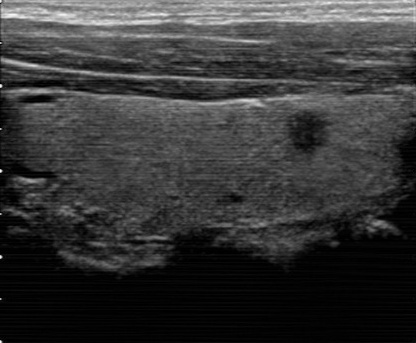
B-mode thyroid ultrasound.
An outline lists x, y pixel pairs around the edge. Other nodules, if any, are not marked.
Ultrasound: A nodule is marked at [307, 109, 288, 120, 286, 141, 297, 153, 312, 159, 326, 147, 325, 117]. Its width is about a tenth of the image's.
Biopsy: malignant.